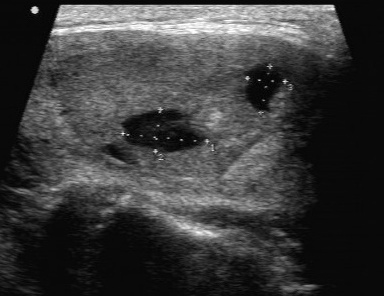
Still image from a thyroid ultrasound examination.
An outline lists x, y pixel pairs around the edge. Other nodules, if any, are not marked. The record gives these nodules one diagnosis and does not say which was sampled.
{"nodules": [{"outline": [121, 125, 127, 142, 135, 147, 156, 154, 180, 154, 193, 147, 209, 142, 210, 136, 188, 115, 163, 108, 150, 108, 131, 113]}, {"outline": [265, 62, 252, 67, 245, 76, 243, 93, 249, 105, 259, 113, 277, 114, 284, 109, 289, 101, 293, 85, 291, 70, 284, 66, 272, 62]}], "recorded_diagnosis": "benign"}